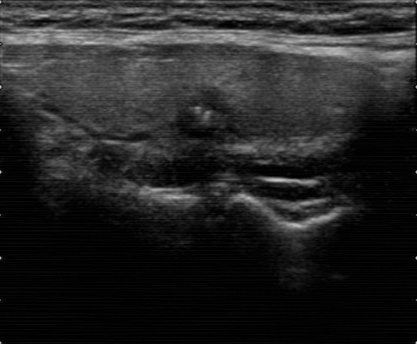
B-mode thyroid ultrasound.
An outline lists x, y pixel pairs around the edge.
A thyroid nodule, malignant on biopsy, at [175, 101, 169, 126, 169, 131, 175, 140, 196, 141, 220, 146, 229, 146, 240, 140, 244, 128, 228, 93, 217, 87, 199, 86, 195, 87, 190, 95].